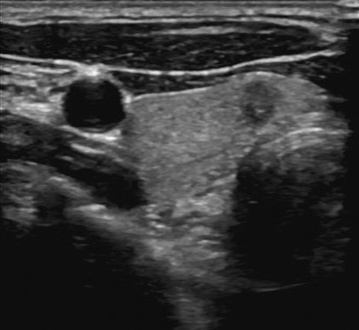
Grey-scale thyroid ultrasound image.
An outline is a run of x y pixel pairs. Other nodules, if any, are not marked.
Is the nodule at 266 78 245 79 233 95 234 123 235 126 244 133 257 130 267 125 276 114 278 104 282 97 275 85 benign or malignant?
Malignant.